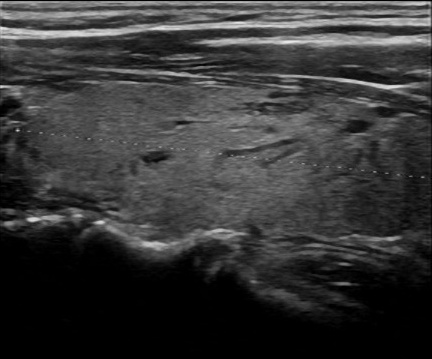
Grey-scale thyroid ultrasound image.
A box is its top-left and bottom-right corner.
A focal thyroid nodule is seen at (116, 83), (432, 242). Benign on needle biopsy.